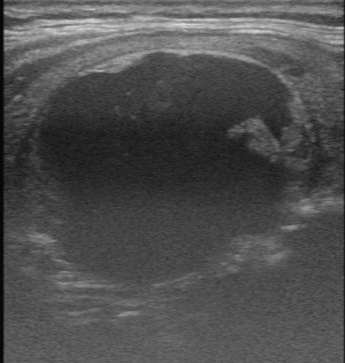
B-mode ultrasound of the thyroid.
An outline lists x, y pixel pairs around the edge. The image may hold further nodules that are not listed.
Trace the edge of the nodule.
[278, 63, 212, 38, 146, 38, 95, 50, 43, 77, 20, 113, 16, 193, 44, 277, 85, 304, 147, 308, 249, 272, 290, 239, 308, 208, 319, 151, 314, 121]
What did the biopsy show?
Benign.